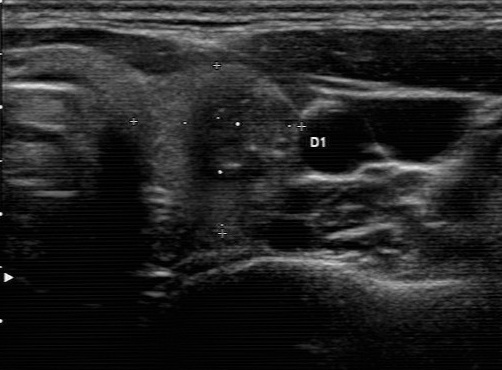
Still image from a thyroid ultrasound examination.
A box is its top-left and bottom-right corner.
There is a thyroid nodule at (184, 79), (304, 183). Malignant on needle biopsy.